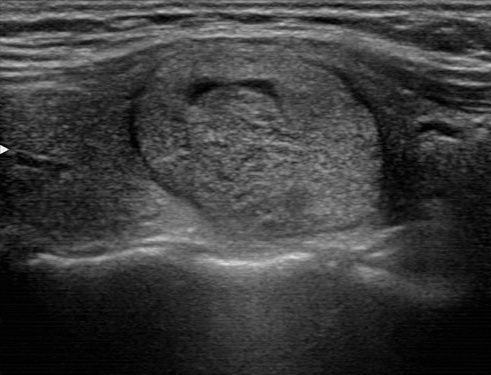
Still image from a thyroid ultrasound examination.
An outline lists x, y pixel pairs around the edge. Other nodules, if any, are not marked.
{"nodules": [{"outline": [141, 81, 133, 129, 143, 158, 221, 232, 237, 237, 316, 233, 367, 213, 381, 179, 378, 122, 333, 70, 263, 42, 202, 41, 168, 54]}], "biopsy": "benign"}